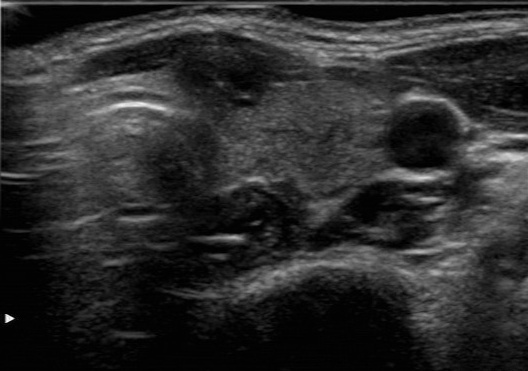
B-mode thyroid ultrasound.
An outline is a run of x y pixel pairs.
A nodule is marked at 314 72 311 61 231 32 205 30 152 36 77 57 62 86 171 67 174 85 195 103 211 111 238 114 257 107 273 87 311 82. Its width is about half of the image's. Needle biopsy: malignant.